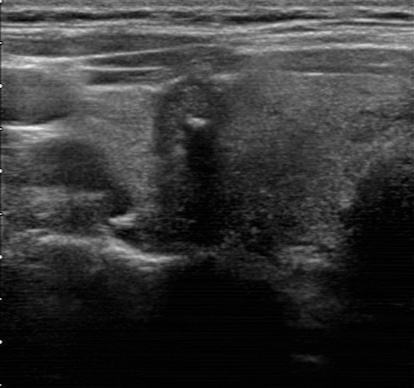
Neck ultrasound showing the thyroid, grey scale.
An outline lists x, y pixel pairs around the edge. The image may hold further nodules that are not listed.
Location: [217, 83, 199, 78, 181, 80, 158, 96, 153, 117, 152, 144, 153, 151, 161, 159, 188, 153, 206, 145, 223, 133, 231, 115, 231, 105, 225, 91]
Cytology: malignant